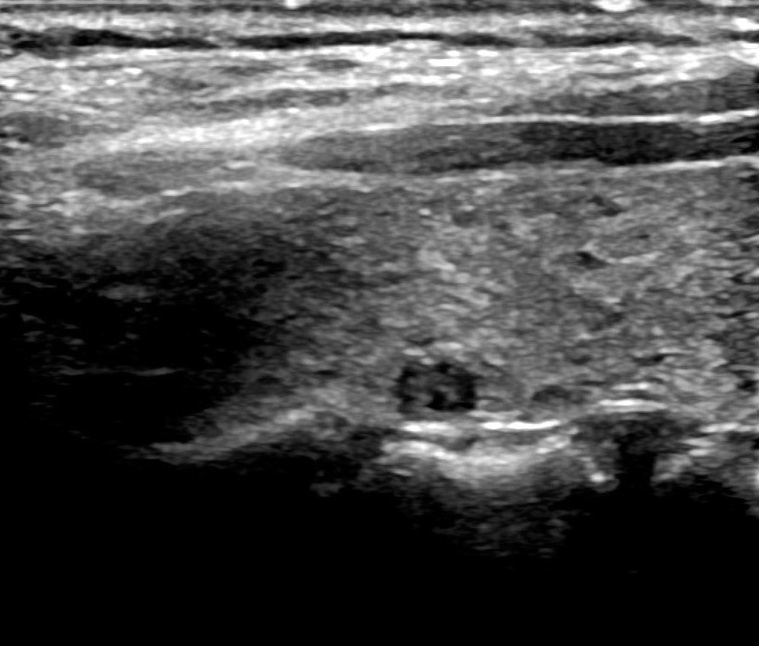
Neck ultrasound showing the thyroid, grey scale.
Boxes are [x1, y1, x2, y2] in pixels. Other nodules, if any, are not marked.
Nodule: [391, 356, 481, 424]
Recorded diagnosis: benign